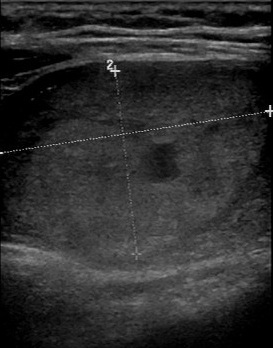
B-mode thyroid ultrasound.
Calipers are visible.
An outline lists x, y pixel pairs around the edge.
Thyroid nodule: [267, 63, 246, 57, 116, 58, 65, 64, 24, 86, 0, 112, 4, 234, 55, 260, 122, 277, 150, 276, 185, 262, 230, 225, 265, 173, 273, 134]. Biopsy result: benign.